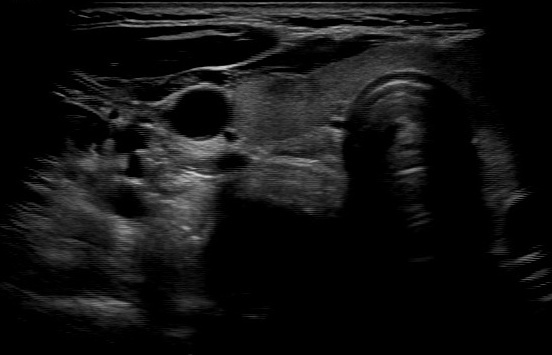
Still image from a thyroid ultrasound examination.
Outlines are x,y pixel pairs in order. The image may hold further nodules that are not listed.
A focal thyroid nodule is seen at [264,88,264,95,269,101,277,105,290,108,306,107,316,102,320,94,319,84,310,77,303,75,278,76,270,80]. It is recorded as benign.